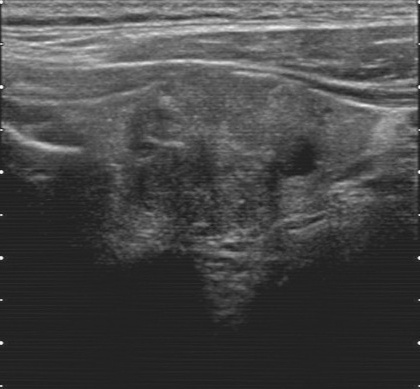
B-mode ultrasound of the thyroid.
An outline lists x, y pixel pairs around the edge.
Ultrasound: Thyroid nodule: [126, 107, 117, 148, 121, 194, 130, 210, 161, 227, 215, 236, 287, 232, 312, 224, 336, 197, 344, 158, 342, 112, 329, 95, 311, 86, 240, 70, 185, 72, 161, 79].
Biopsy: malignant.